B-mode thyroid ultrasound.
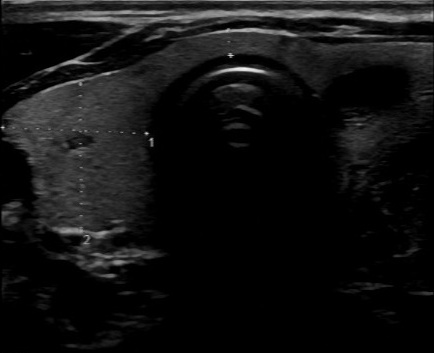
The image carries calipers.
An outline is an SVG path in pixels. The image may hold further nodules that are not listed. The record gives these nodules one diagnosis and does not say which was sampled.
Location 1: M52 141L54 149L63 153L77 151L93 144L89 135L82 131L61 132Z
Location 2: M328 68L325 86L330 106L333 111L348 119L376 121L400 109L409 101L412 91V75L402 64L356 54L340 58Z
Diagnosis: benign (for the image as a whole)